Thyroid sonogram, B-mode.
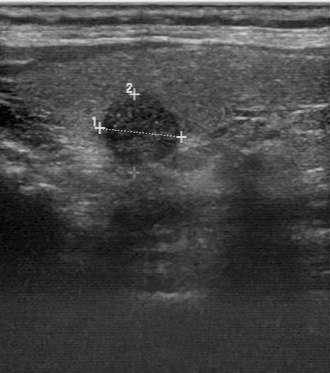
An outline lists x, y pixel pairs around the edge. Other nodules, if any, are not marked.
{"nodules": [{"outline": [137, 93, 120, 97, 109, 105, 100, 130, 108, 152, 120, 164, 133, 172, 164, 159, 178, 146, 180, 138, 178, 121, 170, 110]}], "biopsy": "malignant"}